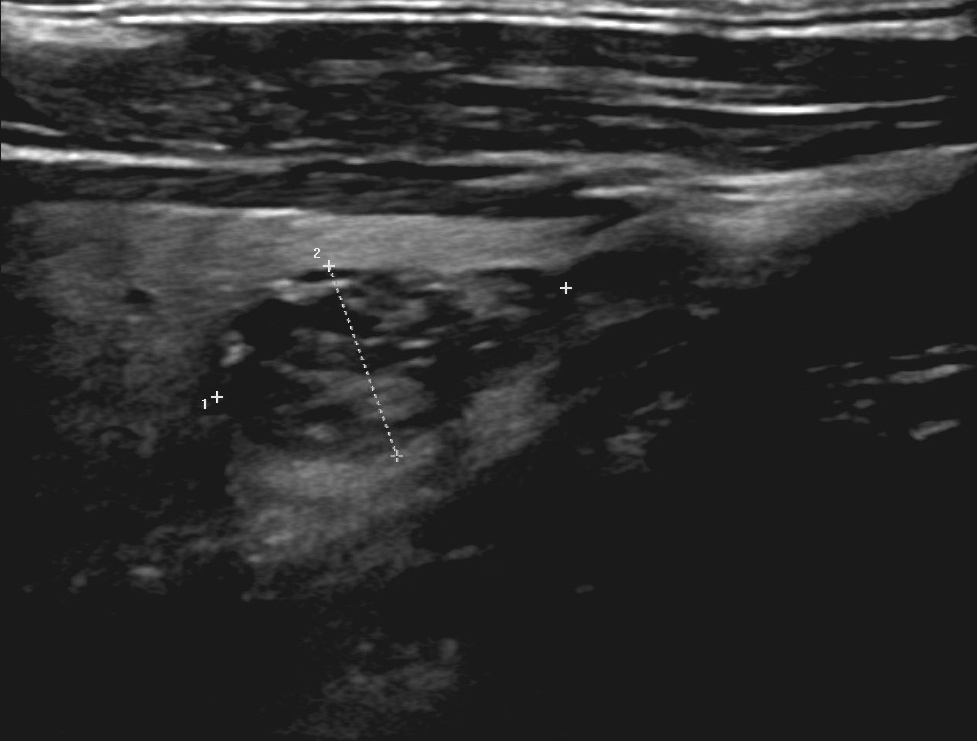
Neck ultrasound showing the thyroid, grey scale.
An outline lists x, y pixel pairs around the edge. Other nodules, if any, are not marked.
{"nodules": [{"outline": [693, 242, 678, 227, 652, 225, 554, 263, 300, 263, 216, 311, 189, 368, 243, 439, 281, 459, 395, 459, 517, 376, 631, 317, 683, 274]}], "biopsy": "benign"}